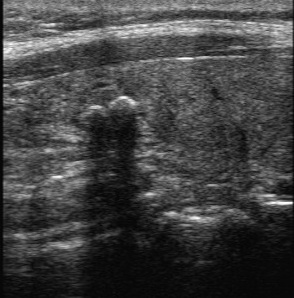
Thyroid sonogram, B-mode.
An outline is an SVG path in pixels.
Nodule: M76 107V115L81 120L88 122H105L118 119L136 118L143 112L144 100L135 88L120 80L111 78L93 79L86 86Z
Biopsy result: benign